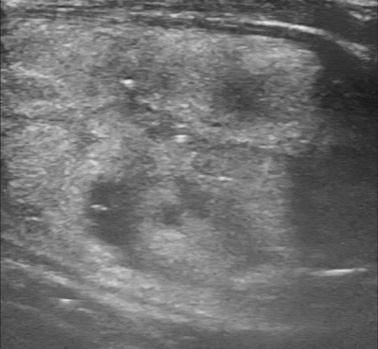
B-mode ultrasound of the thyroid.
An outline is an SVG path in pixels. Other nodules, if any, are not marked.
Thyroid nodule: M117 21L95 51L80 121L79 199L94 245L117 265L202 291L338 294L363 284L378 253L375 101L356 55L290 28L163 14Z. Cytology from needle biopsy was benign.